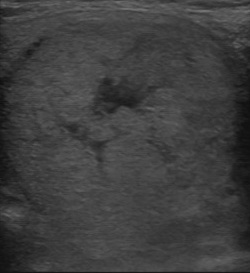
B-mode ultrasound of the thyroid.
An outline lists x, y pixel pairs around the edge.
Ultrasound: A focal thyroid nodule is seen at [79, 9, 51, 19, 1, 72, 0, 163, 22, 213, 70, 248, 131, 253, 221, 219, 248, 199, 250, 52, 184, 13].
Biopsy: malignant.